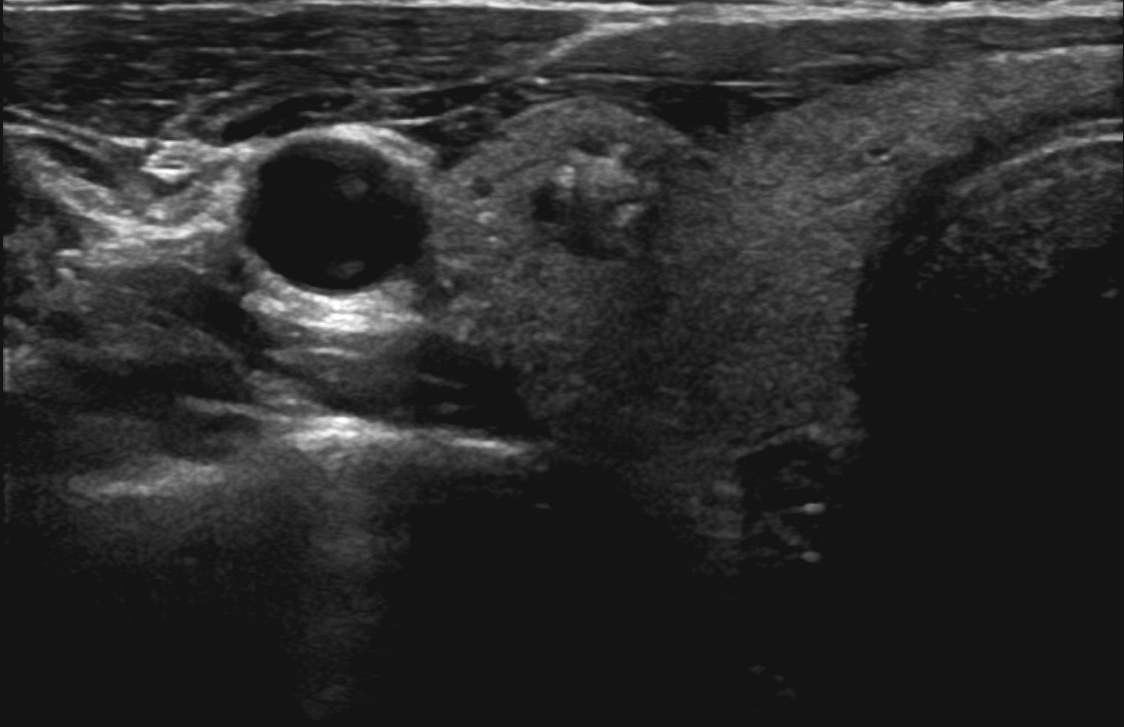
Neck ultrasound showing the thyroid, grey scale.
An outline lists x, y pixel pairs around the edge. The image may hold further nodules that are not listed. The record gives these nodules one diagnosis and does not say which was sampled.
{"nodules": [{"outline": [540, 158, 534, 205, 542, 230, 573, 256, 611, 266, 652, 257, 675, 228, 676, 189, 664, 158, 629, 137, 573, 135]}, {"outline": [791, 435, 759, 448, 740, 465, 731, 496, 734, 532, 737, 539, 765, 560, 805, 569, 840, 548, 859, 514, 854, 478, 841, 452, 814, 437]}], "recorded_diagnosis": "malignant"}